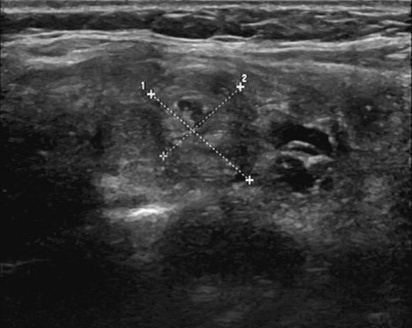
Grey-scale thyroid ultrasound image.
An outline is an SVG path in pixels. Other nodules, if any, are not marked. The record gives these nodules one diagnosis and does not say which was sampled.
Finding: Three nodules are marked, from left to right: M143 84L137 130L156 170L178 189L244 178L251 155L250 104L234 79L179 70L157 74Z; M281 110L270 117L264 139V168L281 194L306 204L329 191L339 153L333 136L315 112L299 113Z; M396 83H369L350 91L337 101L340 130L354 153L382 152L402 139L405 111L402 91Z.
Diagnosis on record: benign, recorded for the image as a whole.